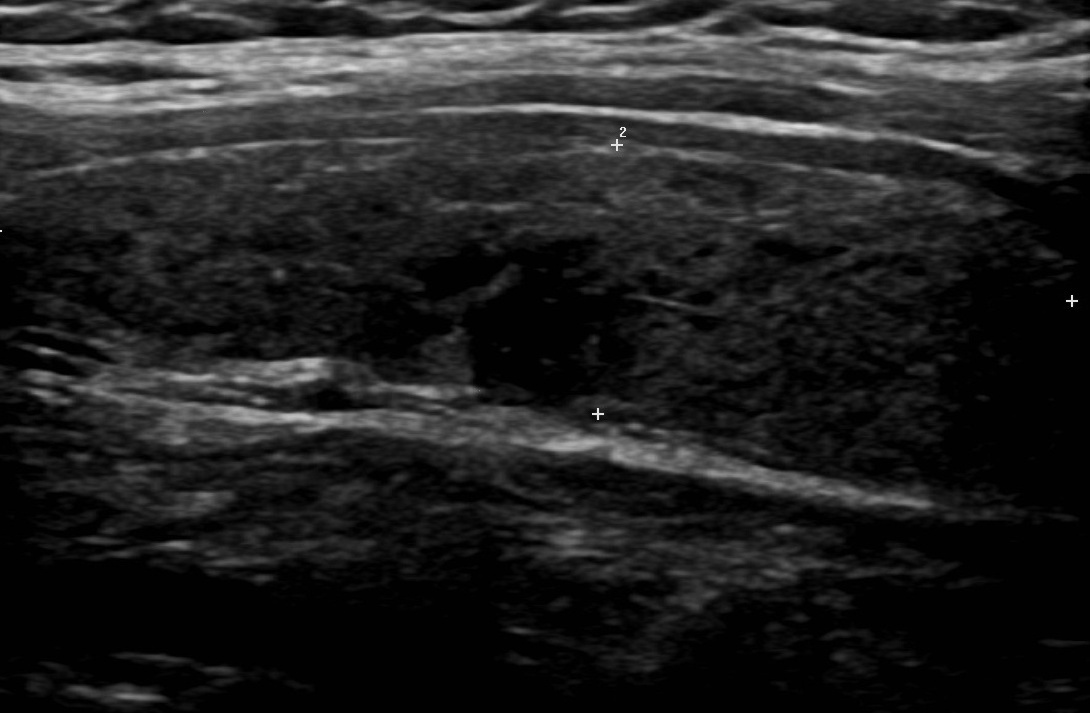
B-mode thyroid ultrasound.
Calipers have been placed.
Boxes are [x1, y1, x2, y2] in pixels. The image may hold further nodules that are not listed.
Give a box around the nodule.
[454, 248, 655, 415]
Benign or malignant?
Cytology from needle biopsy was malignant.